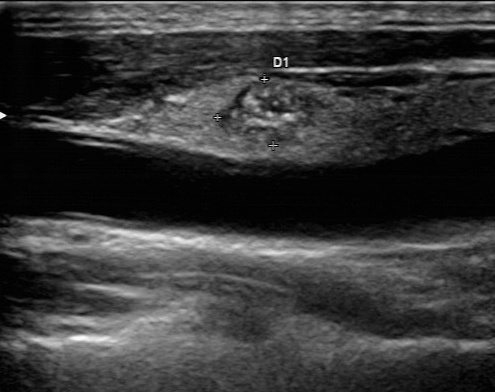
Neck ultrasound showing the thyroid, grey scale.
Calipers are visible.
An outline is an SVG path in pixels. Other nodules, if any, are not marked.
nodule: M217 115L228 136L262 147L274 148L287 146L305 138L331 105L320 97L311 96L278 81L263 78L243 86Z
biopsy: benign